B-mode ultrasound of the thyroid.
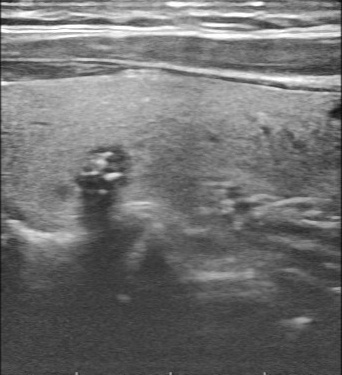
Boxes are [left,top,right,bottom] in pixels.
Ultrasound: A nodule is marked at [72,143,133,200].
Biopsy: malignant.